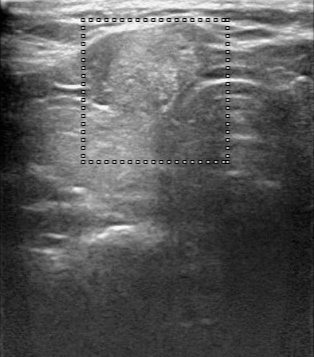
Still image from a thyroid ultrasound examination.
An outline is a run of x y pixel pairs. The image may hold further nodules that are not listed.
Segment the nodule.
202 28 193 22 179 21 107 33 75 52 70 59 72 77 87 90 87 101 106 107 120 118 138 125 149 123 176 105 208 69 211 52
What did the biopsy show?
Malignant.